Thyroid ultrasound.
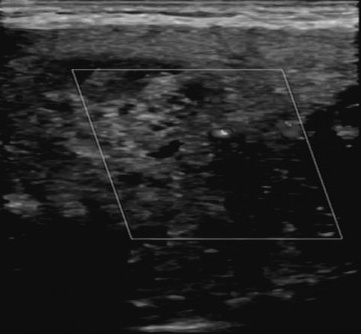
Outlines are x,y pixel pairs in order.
Benign nodule (needle biopsy): [0,79,0,210,18,220,138,240,182,235,286,201,314,168,302,108,272,82,178,59,66,58,19,65].